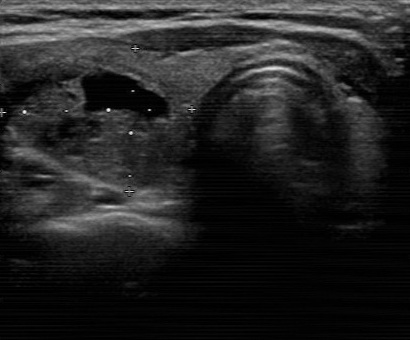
B-mode ultrasound of the thyroid.
The image carries calipers.
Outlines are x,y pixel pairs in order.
Benign nodule (needle biopsy): [3,111,2,136,8,144,121,186,142,184,155,173,169,137,170,105,161,94,128,74,112,70,82,70,50,79,22,93]. Its width is about two fifths of the image's.